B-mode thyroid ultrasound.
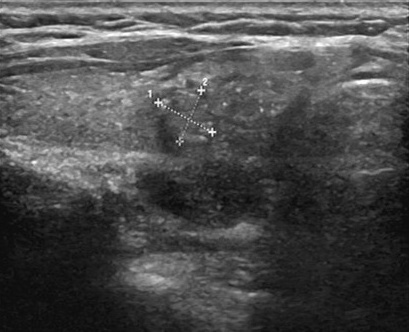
Calipers have been placed.
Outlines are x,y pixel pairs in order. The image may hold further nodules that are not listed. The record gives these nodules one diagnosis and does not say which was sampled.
Ultrasound: A lobed area that may be several touching nodules is marked at [284,91,266,72,221,73,205,83,205,106,188,90,161,99,155,109,159,138,169,146,191,146,211,139,212,125,208,110,235,123,259,125,283,113].
Diagnosis: malignant, recorded for the image as a whole.